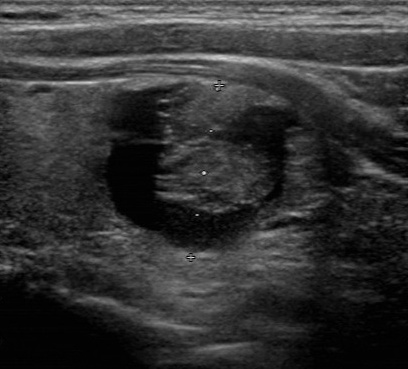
Grey-scale thyroid ultrasound image.
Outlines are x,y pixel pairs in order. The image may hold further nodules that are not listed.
There is a thyroid nodule at [117,86,106,96,108,151,94,169,95,184,116,215,133,227,162,234,183,253,233,254,246,245,282,203,287,139,315,128,281,94,234,82,187,78,139,89]. Biopsy result: benign.